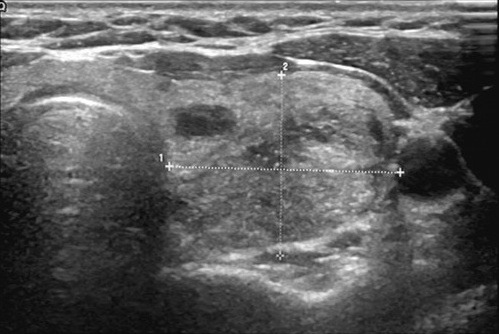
Neck ultrasound showing the thyroid, grey scale.
Calipers have been placed.
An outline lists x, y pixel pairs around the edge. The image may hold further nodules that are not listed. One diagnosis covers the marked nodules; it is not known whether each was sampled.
Two nodules are marked, from left to right: [172, 112, 177, 127, 180, 132, 187, 138, 211, 138, 220, 136, 229, 130, 233, 122, 231, 111, 226, 105, 208, 100, 191, 101, 180, 104, 175, 107]; [385, 121, 356, 103, 339, 99, 291, 101, 267, 115, 245, 137, 235, 155, 238, 199, 248, 217, 268, 234, 301, 235, 358, 216, 390, 186, 398, 170, 398, 141]. One diagnosis is recorded for this image: benign.